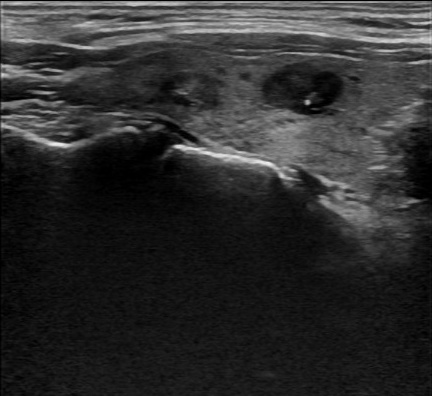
Thyroid sonogram, B-mode.
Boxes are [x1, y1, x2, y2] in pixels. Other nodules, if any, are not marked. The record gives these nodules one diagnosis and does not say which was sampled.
{"nodules": [{"box": [154, 69, 229, 109]}, {"box": [262, 66, 348, 115]}], "recorded_diagnosis": "benign"}